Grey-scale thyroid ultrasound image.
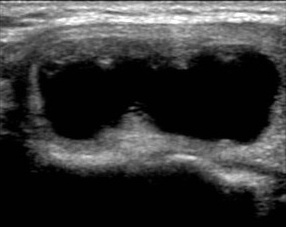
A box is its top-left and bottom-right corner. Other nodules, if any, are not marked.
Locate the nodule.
(24, 33), (286, 156)
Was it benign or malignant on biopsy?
Cytology from needle biopsy was benign.